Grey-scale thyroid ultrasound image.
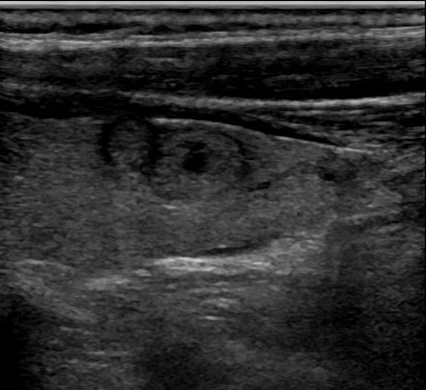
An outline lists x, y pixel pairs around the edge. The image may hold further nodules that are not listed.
Finding: A focal thyroid nodule is seen at [93, 142, 94, 164, 110, 176, 112, 186, 122, 191, 145, 192, 185, 206, 210, 202, 244, 186, 258, 159, 256, 145, 197, 122, 158, 122, 137, 106, 129, 106, 103, 120].
Biopsy outcome: malignant.